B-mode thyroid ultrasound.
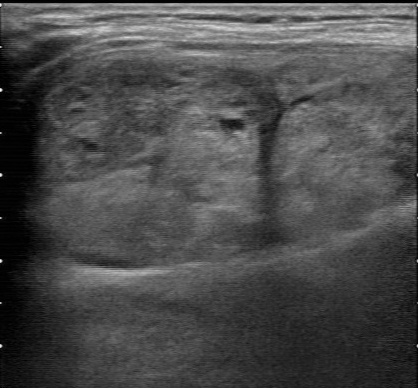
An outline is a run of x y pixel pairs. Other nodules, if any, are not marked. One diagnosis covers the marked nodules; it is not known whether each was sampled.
There are two marked nodules (left to right): 47 81 24 205 62 248 112 260 172 257 250 228 259 192 259 138 246 88 207 65 141 59; 389 92 347 85 297 94 273 110 266 152 264 209 281 230 327 230 380 208 402 185 406 121. The diagnosis recorded for this image is benign.